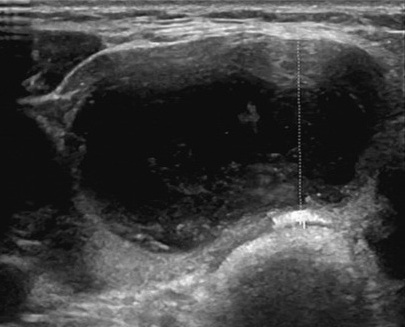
Neck ultrasound showing the thyroid, grey scale.
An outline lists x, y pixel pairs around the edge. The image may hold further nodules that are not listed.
{"nodules": [{"outline": [376, 66, 347, 44, 282, 32, 103, 54, 83, 65, 68, 91, 65, 123, 77, 187, 114, 233, 154, 252, 184, 253, 248, 215, 350, 200, 365, 191, 388, 142, 388, 99]}], "biopsy": "benign"}